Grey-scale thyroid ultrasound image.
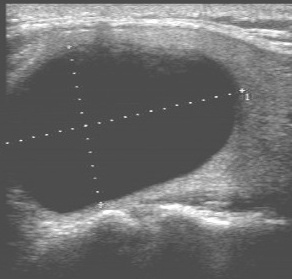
The image carries calipers.
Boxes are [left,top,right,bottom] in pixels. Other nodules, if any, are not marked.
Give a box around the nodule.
[0,41,236,213]
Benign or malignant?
It was benign on biopsy.